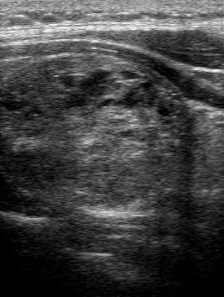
Thyroid sonogram, B-mode.
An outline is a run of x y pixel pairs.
Finding: A focal thyroid nodule is seen at 2 76 0 175 29 196 70 213 168 219 187 213 189 108 167 75 115 53 68 49 34 58.
Biopsy outcome: benign.